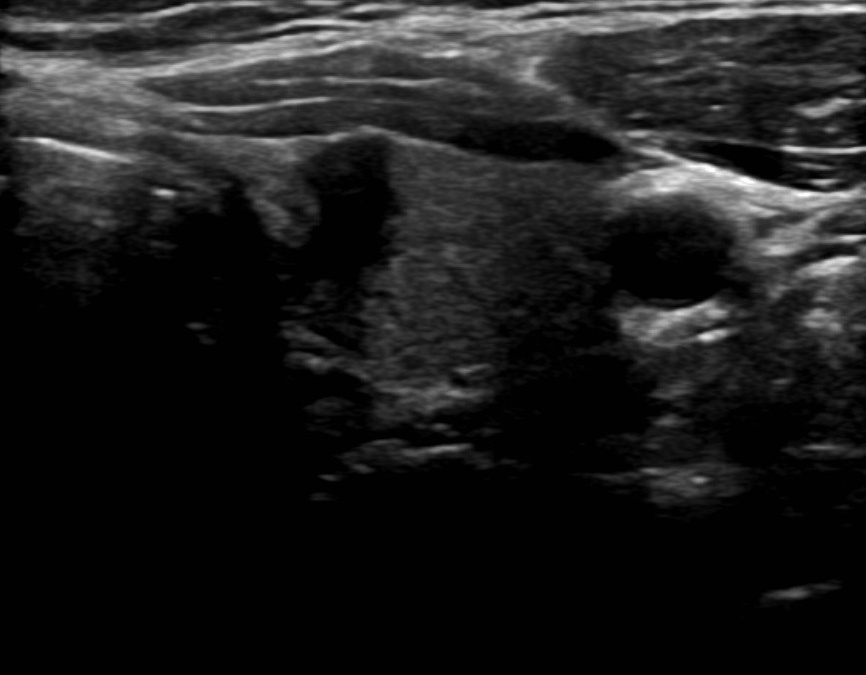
Still image from a thyroid ultrasound examination.
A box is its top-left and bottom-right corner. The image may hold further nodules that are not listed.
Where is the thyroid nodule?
(281, 129), (404, 368)
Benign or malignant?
Cytology from needle biopsy was malignant.